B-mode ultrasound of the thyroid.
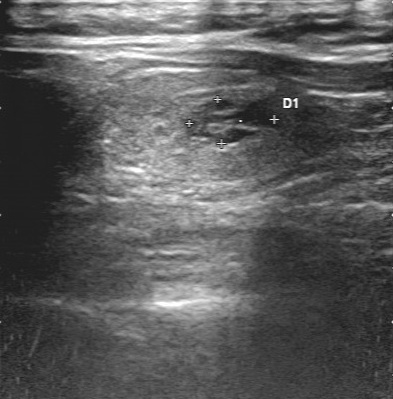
The image carries calipers.
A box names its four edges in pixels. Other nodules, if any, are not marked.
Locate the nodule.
left=181, top=102, right=275, bottom=154
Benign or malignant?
Benign.